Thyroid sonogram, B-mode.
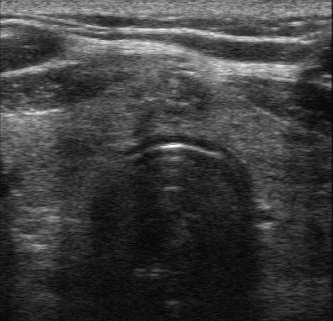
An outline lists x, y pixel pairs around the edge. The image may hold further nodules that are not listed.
A nodule is marked at [210, 81, 199, 74, 187, 71, 162, 71, 138, 78, 128, 84, 128, 95, 121, 108, 135, 121, 130, 135, 131, 140, 171, 129, 200, 130, 210, 121, 216, 106, 216, 94]. Its width is about a quarter of the image's. Cytology from needle biopsy was malignant.